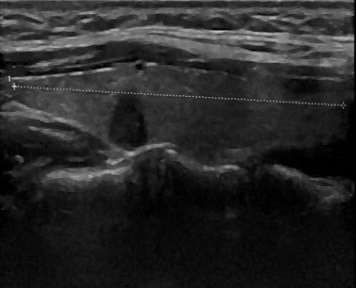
Thyroid sonogram, B-mode.
The image carries calipers.
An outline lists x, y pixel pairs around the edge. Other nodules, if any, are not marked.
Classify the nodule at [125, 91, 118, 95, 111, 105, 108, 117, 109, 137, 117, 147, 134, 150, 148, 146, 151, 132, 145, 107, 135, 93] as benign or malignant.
It was malignant on biopsy.